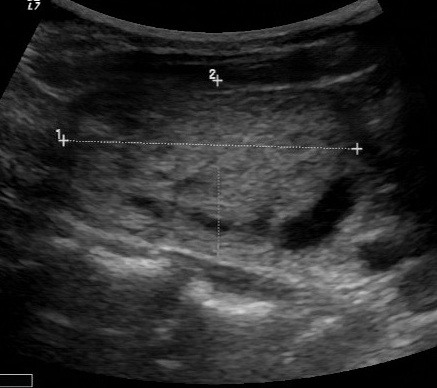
B-mode ultrasound of the thyroid.
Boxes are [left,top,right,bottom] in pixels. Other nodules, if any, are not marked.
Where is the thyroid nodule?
[57,59,359,250]
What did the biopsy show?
Benign.